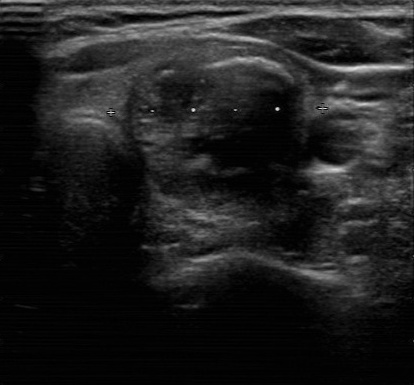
B-mode thyroid ultrasound.
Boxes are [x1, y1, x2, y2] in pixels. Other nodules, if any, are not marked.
{"nodules": [{"box": [120, 54, 307, 209]}], "biopsy": "malignant"}